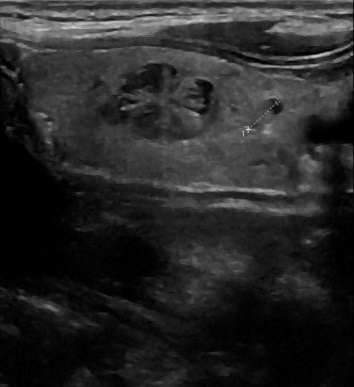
Grey-scale thyroid ultrasound image.
Calipers are visible.
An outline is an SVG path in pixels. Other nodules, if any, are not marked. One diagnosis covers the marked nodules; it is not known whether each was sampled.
There are two marked nodules (left to right): M85 87L95 110L110 127L125 138L158 145L201 139L216 125L224 109L220 90L210 78L160 61L143 60L123 71L100 72Z; M265 97L263 104L273 116L283 114L286 104L281 99L274 97Z. One diagnosis is recorded for this image: benign.